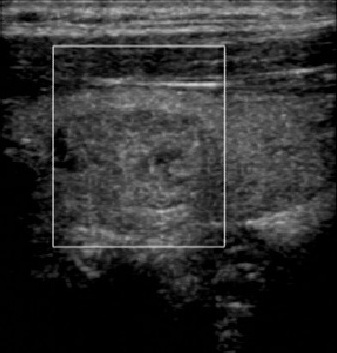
Still image from a thyroid ultrasound examination.
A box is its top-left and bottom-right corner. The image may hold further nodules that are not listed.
A nodule is marked at (59, 108), (222, 232). It spans about half of the image width. Needle biopsy: benign.